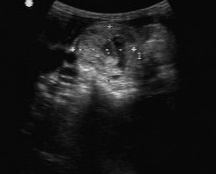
B-mode ultrasound of the thyroid.
Calipers have been placed.
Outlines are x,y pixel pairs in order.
There is a thyroid nodule at [89,22,74,38,74,50,77,57,93,70,110,78,123,76,135,58,138,37,136,28,111,20,94,20]. It was benign on biopsy.